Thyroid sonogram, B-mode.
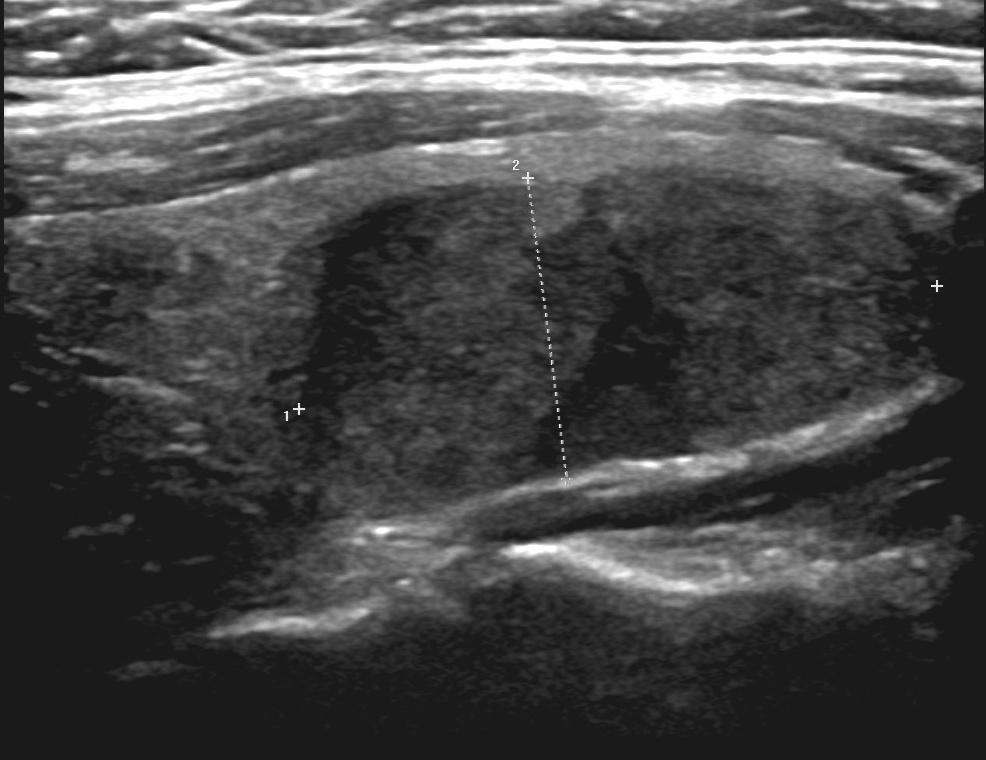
Calipers have been placed.
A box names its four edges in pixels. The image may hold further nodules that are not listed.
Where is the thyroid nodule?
left=262, top=158, right=941, bottom=517
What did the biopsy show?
Needle biopsy: benign.